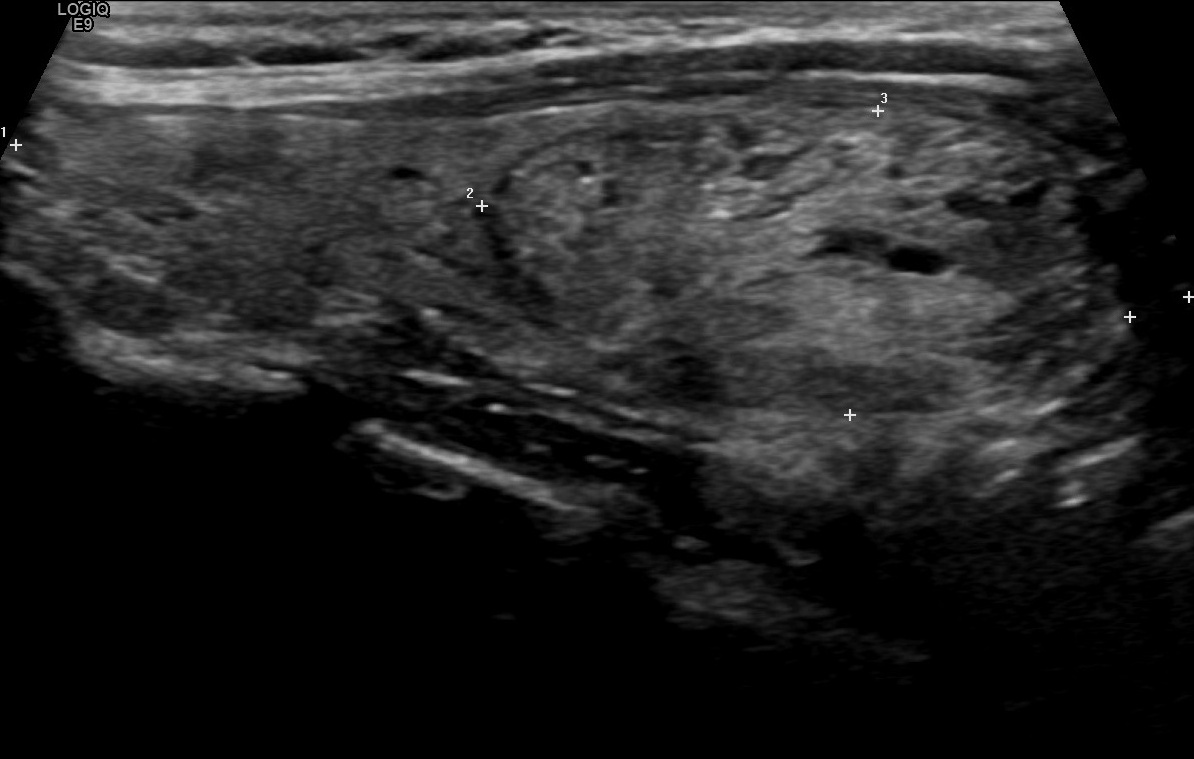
B-mode thyroid ultrasound.
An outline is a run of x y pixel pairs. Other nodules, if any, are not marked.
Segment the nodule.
470 198 504 318 606 389 733 431 975 425 1078 379 1140 292 1143 246 1123 195 1067 145 1004 118 865 102 576 118 524 144
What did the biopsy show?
Benign.